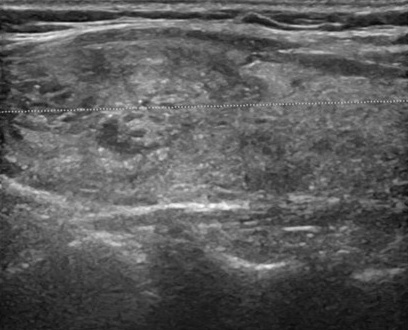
B-mode thyroid ultrasound.
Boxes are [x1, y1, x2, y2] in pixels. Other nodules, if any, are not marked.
{"nodules": [{"box": [1, 41, 255, 168]}], "biopsy": "benign"}